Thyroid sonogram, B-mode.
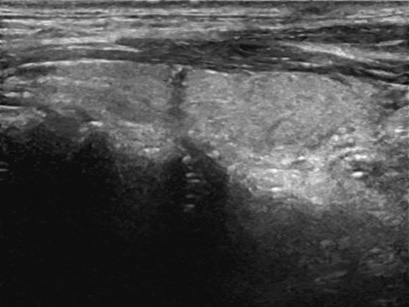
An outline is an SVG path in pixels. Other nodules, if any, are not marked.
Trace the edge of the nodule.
M180 89L183 120L196 142L229 159L266 165L333 159L375 139L389 108L381 85L355 75L199 69L187 75Z
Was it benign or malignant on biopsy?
Biopsy result: benign.